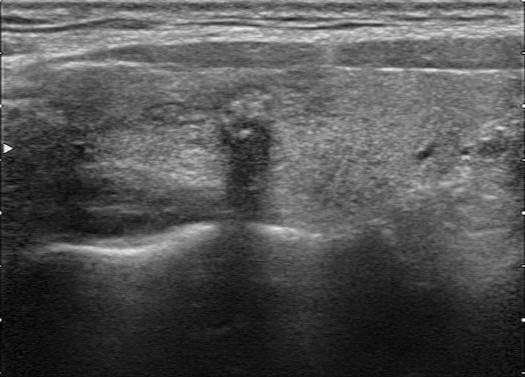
B-mode thyroid ultrasound.
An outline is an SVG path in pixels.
The nodule is at M266 81L247 82L230 89L219 100L216 112L217 124L236 138L249 135L261 126L274 120L280 108L279 99Z. Biopsy result: malignant.